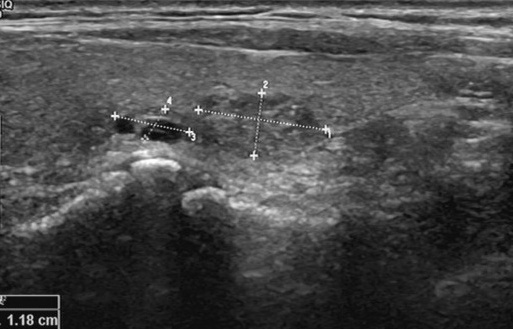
Grey-scale thyroid ultrasound image.
Calipers are visible.
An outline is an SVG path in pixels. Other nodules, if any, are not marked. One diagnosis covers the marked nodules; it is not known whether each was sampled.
Ultrasound: A lobed area that may be several touching nodules is marked at M114 111V129L122 139L159 146H184L192 140L204 152L266 166L307 162L320 155L336 135L330 121L307 103L278 89L227 80L199 85L192 136L188 118L164 102L126 100Z.
Diagnosis: benign, recorded for the image as a whole.